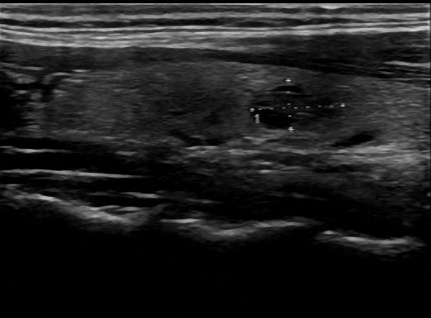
Still image from a thyroid ultrasound examination.
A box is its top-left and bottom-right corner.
Finding: There is a thyroid nodule at (248, 77), (358, 134).
Biopsy outcome: benign.